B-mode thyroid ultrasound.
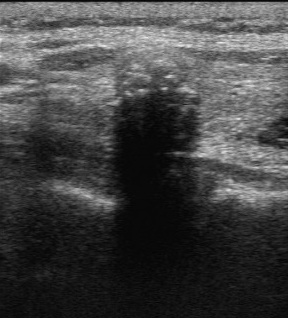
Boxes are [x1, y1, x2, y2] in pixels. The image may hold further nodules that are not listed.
Thyroid nodule: [116, 51, 203, 137].